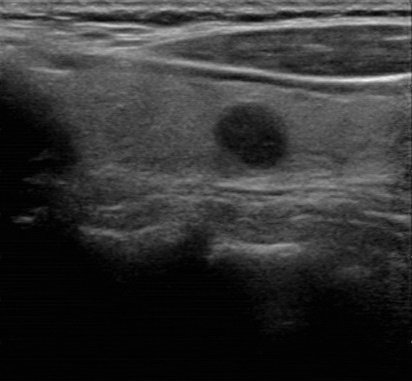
Still image from a thyroid ultrasound examination.
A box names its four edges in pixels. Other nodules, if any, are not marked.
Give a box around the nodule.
left=212, top=102, right=292, bottom=171
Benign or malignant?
Biopsy result: malignant.